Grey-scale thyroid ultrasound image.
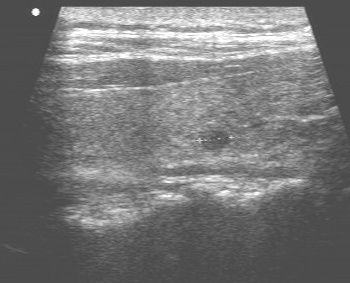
The image carries calipers.
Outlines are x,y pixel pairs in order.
Ultrasound: A nodule is marked at [190,134,191,143,199,150,205,153,214,154,223,149,231,147,232,135,223,129,215,127,202,128].
Diagnosis: benign.